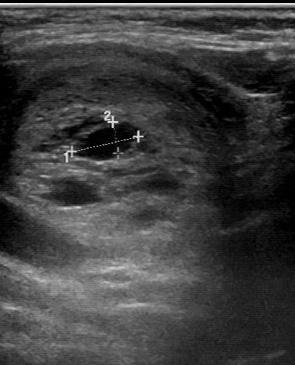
Grey-scale thyroid ultrasound image.
Calipers have been placed.
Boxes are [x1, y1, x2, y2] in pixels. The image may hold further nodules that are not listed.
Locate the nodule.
[2, 77, 220, 242]
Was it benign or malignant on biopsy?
Benign.